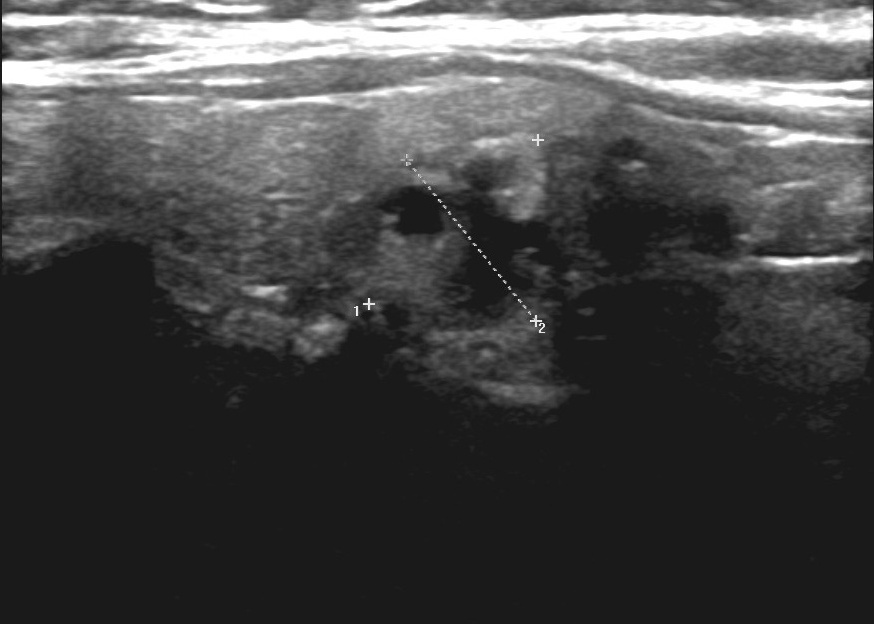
B-mode thyroid ultrasound.
Calipers have been placed.
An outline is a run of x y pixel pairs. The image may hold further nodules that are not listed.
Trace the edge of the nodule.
554 142 529 131 467 132 437 141 388 168 351 225 358 305 391 337 435 355 509 352 539 339 555 300 563 240 562 176
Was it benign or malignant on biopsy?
Benign on needle biopsy.